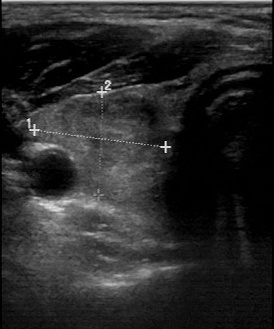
B-mode thyroid ultrasound.
The image carries calipers.
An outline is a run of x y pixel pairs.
Nodule: 63 101 56 118 55 134 66 150 82 164 98 168 122 168 143 159 157 141 156 111 136 95 119 92 86 92
Biopsy result: benign